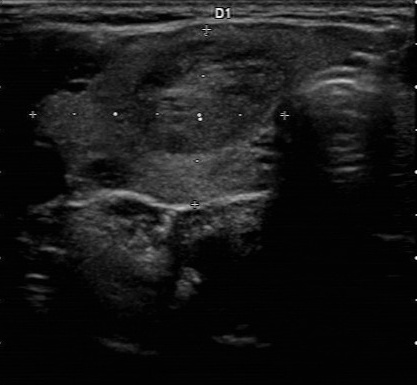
Thyroid sonogram, B-mode.
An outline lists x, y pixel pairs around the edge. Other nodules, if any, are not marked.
Findings: The nodule is at [296, 56, 264, 37, 211, 33, 182, 39, 156, 52, 134, 81, 132, 99, 139, 133, 155, 149, 177, 156, 232, 149, 262, 127, 296, 80].
Cytology: malignant.